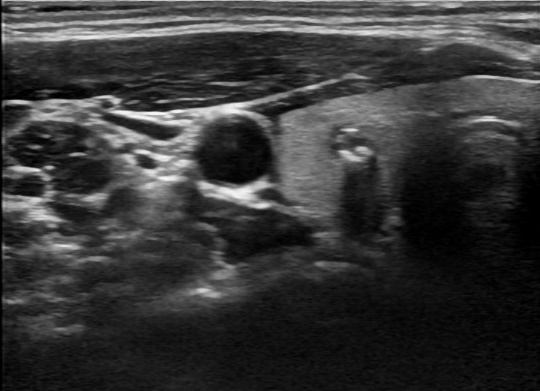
B-mode ultrasound of the thyroid.
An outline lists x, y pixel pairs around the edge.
nodule: [329, 127, 325, 143, 334, 153, 345, 160, 356, 162, 368, 161, 372, 159, 378, 147, 374, 138, 369, 133, 351, 123, 337, 124]
diagnosis: malignant